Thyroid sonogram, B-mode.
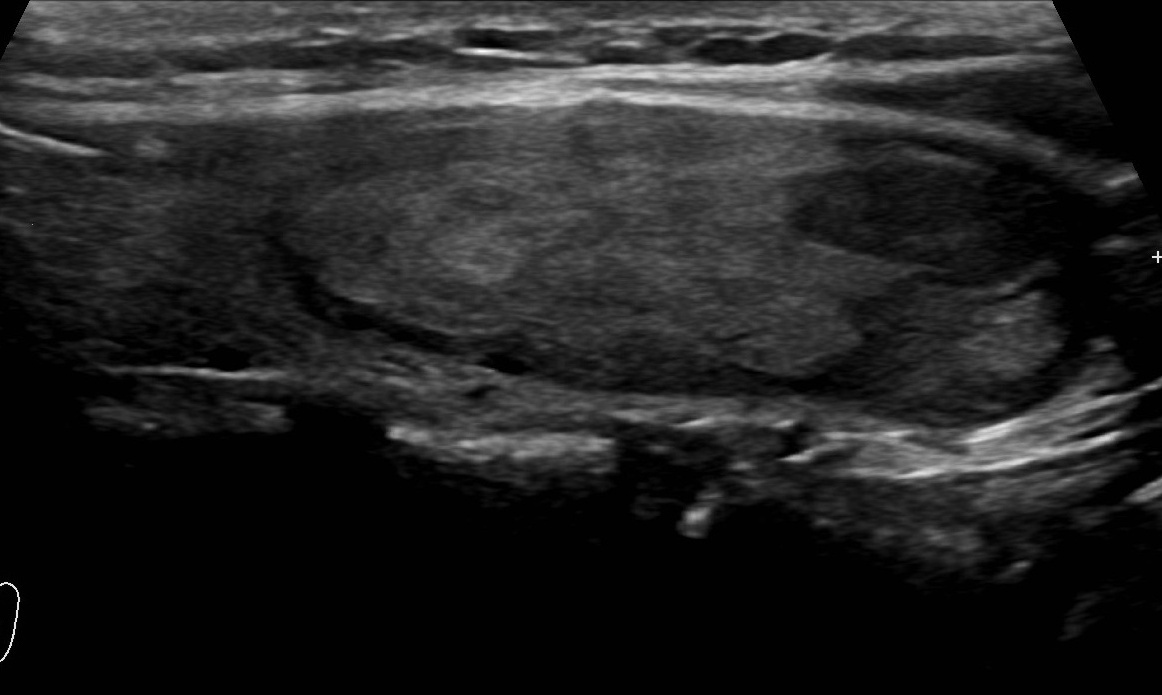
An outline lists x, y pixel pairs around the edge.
Nodule: [1084, 316, 1074, 232, 1031, 182, 908, 145, 395, 158, 291, 189, 261, 234, 287, 291, 352, 332, 637, 402, 1006, 420, 1062, 373]
Biopsy result: benign